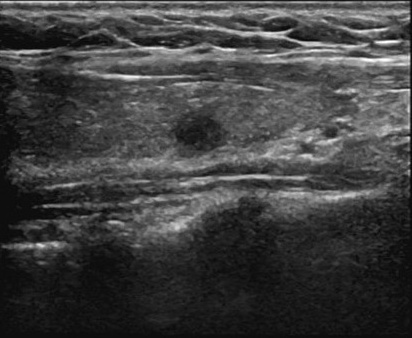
Thyroid sonogram, B-mode.
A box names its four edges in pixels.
Ultrasound: Thyroid nodule: left=170, top=106, right=231, bottom=152.
Biopsy: malignant.